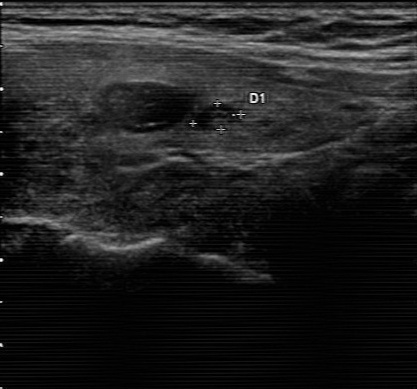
Still image from a thyroid ultrasound examination.
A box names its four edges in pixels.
Benign nodule (needle biopsy): left=96, top=80, right=240, bottom=136.